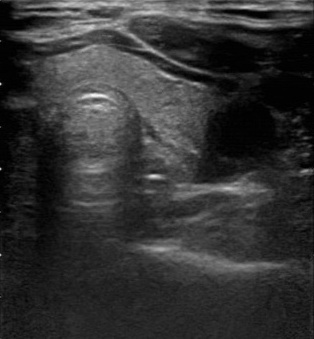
Thyroid sonogram, B-mode.
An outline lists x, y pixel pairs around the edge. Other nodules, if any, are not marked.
{"nodules": [{"outline": [152, 70, 140, 76, 132, 84, 131, 90, 135, 109, 145, 131, 146, 158, 167, 169, 179, 169, 194, 163, 201, 157, 193, 112, 187, 101, 186, 88, 178, 80]}], "biopsy": "benign"}